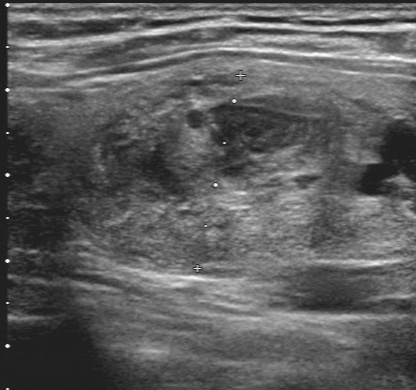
B-mode thyroid ultrasound.
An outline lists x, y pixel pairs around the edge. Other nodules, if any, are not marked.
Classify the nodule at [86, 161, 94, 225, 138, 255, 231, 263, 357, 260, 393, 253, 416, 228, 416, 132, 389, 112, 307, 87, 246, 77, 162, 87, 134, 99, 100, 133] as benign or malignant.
Benign.